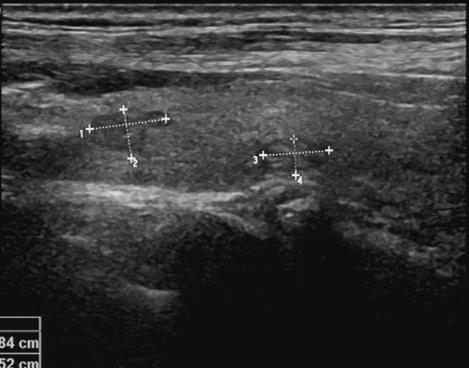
Grey-scale thyroid ultrasound image.
Calipers have been placed.
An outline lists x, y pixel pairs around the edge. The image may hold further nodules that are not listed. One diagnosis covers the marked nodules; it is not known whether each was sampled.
There are two marked nodules (left to right): [86, 128, 91, 137, 101, 145, 119, 153, 130, 154, 147, 150, 163, 141, 168, 134, 170, 122, 161, 112, 156, 110, 123, 109, 102, 112, 92, 117]; [335, 152, 323, 142, 306, 136, 289, 137, 270, 141, 263, 144, 257, 150, 258, 156, 265, 167, 273, 171, 287, 174, 299, 174, 316, 171, 324, 166, 329, 165, 334, 159]. The diagnosis recorded for this image is benign.